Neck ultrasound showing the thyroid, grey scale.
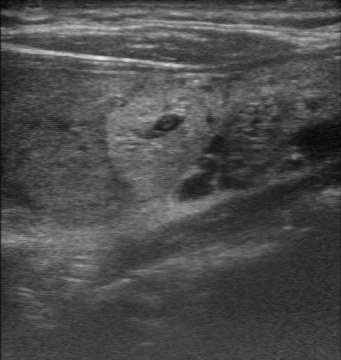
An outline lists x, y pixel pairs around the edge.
Nodule: [188, 85, 153, 84, 137, 87, 108, 113, 104, 121, 106, 155, 112, 185, 120, 201, 168, 199, 177, 194, 202, 167, 212, 142, 212, 111, 207, 99]
Biopsy result: benign